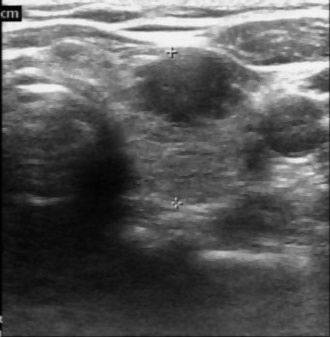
Neck ultrasound showing the thyroid, grey scale.
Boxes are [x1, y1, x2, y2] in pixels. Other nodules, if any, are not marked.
{"nodules": [{"box": [123, 53, 257, 127]}], "biopsy": "malignant"}